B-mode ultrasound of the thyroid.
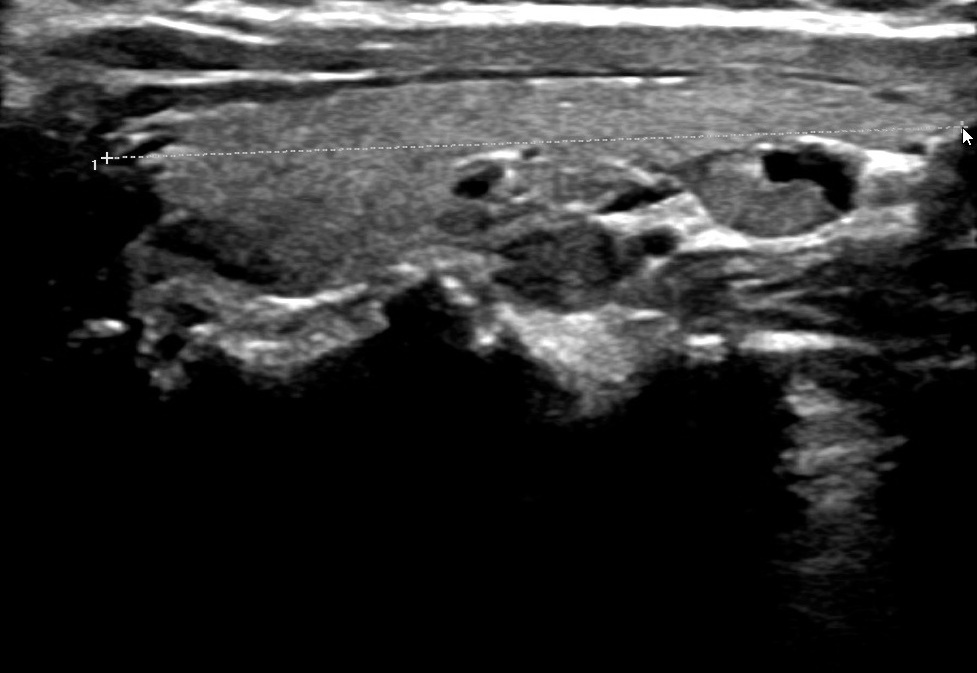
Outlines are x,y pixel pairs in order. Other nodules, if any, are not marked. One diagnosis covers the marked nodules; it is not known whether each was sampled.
Ultrasound: There are two marked nodules (left to right): [433,203,445,233,537,238,650,202,666,177,647,158,617,149,527,139,487,141,458,150]; [688,170,701,213,724,228,752,233,805,233,853,224,872,187,860,161,836,139,776,137,709,142].
Diagnosis: benign, recorded for the image as a whole.